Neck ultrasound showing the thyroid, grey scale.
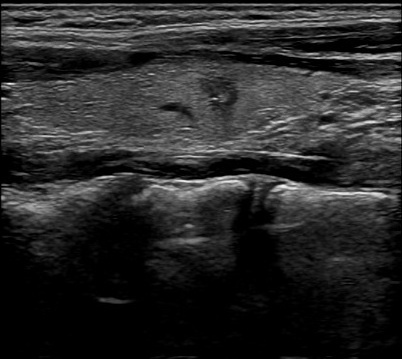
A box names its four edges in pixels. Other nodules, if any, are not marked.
A nodule is marked at left=200, top=78, right=240, bottom=111. The diagnosis on record is malignant.